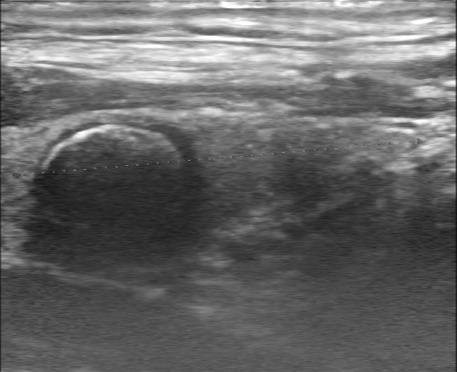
Thyroid ultrasound.
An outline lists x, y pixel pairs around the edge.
Finding: A focal thyroid nodule is seen at [64, 122, 40, 143, 11, 202, 25, 256, 73, 273, 128, 280, 181, 260, 198, 248, 212, 218, 212, 176, 198, 129, 185, 122, 108, 112].
Biopsy outcome: benign.